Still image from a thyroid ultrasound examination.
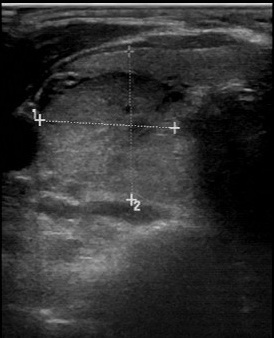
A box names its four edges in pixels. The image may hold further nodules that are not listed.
There is a thyroid nodule at left=41, top=69, right=186, bottom=144. Biopsy result: benign.